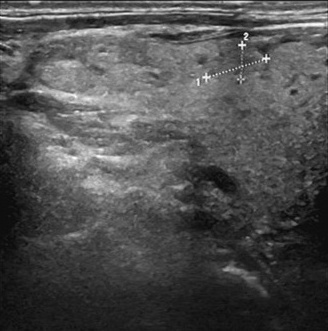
B-mode thyroid ultrasound.
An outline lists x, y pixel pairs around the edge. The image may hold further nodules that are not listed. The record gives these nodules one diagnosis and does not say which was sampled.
{"nodules": [{"outline": [220, 163, 190, 176, 177, 199, 197, 227, 224, 231, 249, 208, 249, 187, 238, 169]}, {"outline": [260, 48, 249, 37, 251, 36, 249, 35, 243, 38, 218, 42, 200, 56, 202, 73, 226, 78, 251, 77, 263, 70]}], "recorded_diagnosis": "benign"}